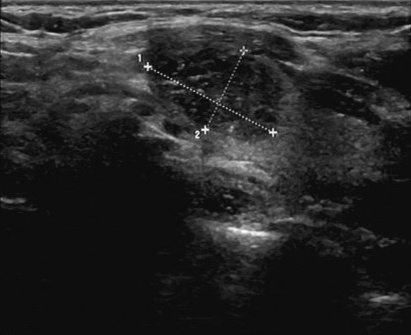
Still image from a thyroid ultrasound examination.
The image carries calipers.
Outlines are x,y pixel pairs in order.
A focal thyroid nodule is seen at [129,59,129,69,146,74,150,95,164,119,186,128,206,144,255,146,275,140,279,132,284,76,260,61,252,50,238,43,179,43,146,48]. Biopsy result: malignant.